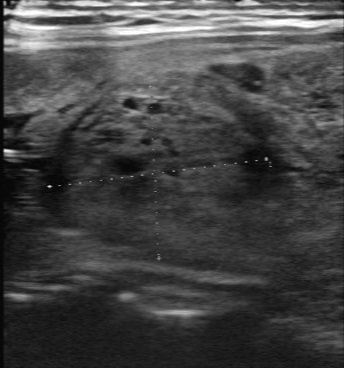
B-mode thyroid ultrasound.
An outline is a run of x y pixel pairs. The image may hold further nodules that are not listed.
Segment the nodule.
115 81 91 97 59 129 43 172 48 208 86 236 157 262 196 261 235 245 270 175 263 107 223 85 168 74
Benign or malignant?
Benign.